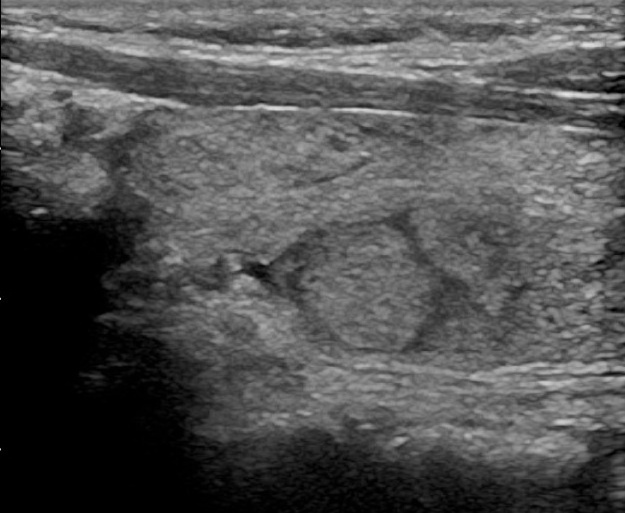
Still image from a thyroid ultrasound examination.
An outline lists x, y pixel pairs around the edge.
Thyroid nodule: [302, 235, 292, 255, 294, 296, 304, 318, 328, 347, 381, 358, 403, 358, 422, 349, 445, 306, 439, 286, 400, 221, 390, 217, 345, 217]. Needle biopsy: benign.